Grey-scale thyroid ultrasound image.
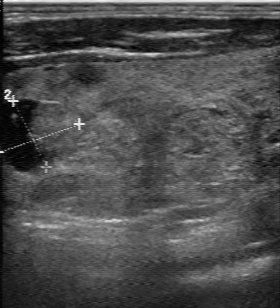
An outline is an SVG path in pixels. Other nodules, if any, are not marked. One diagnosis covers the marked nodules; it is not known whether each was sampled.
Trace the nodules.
There are two marked nodules (left to right): M89 121L62 100L36 96L8 101L0 109V161L7 169L31 174L55 168L71 155L87 137Z; M236 114L214 105L177 111L159 123L153 151L160 178L182 192L213 190L236 185L247 164L251 143L247 127Z.
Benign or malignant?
The diagnosis recorded for this image is benign.